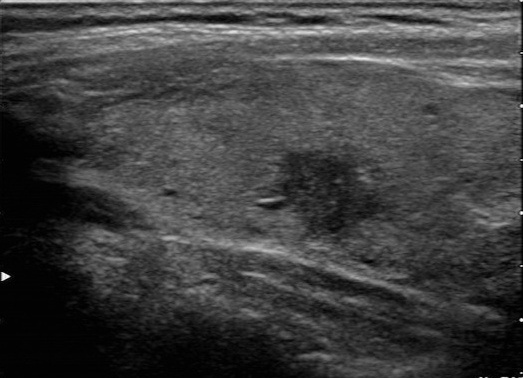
B-mode ultrasound of the thyroid.
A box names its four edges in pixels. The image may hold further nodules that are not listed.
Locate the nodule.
left=267, top=145, right=387, bottom=244
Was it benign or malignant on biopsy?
Malignant.